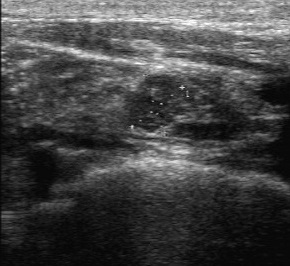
Grey-scale thyroid ultrasound image.
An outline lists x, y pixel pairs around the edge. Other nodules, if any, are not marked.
{"nodules": [{"outline": [124, 89, 123, 118, 127, 125, 143, 132, 194, 143, 235, 143, 247, 137, 252, 130, 250, 119, 232, 103, 228, 83, 222, 75, 202, 75, 180, 69, 155, 69, 133, 78]}], "biopsy": "benign"}